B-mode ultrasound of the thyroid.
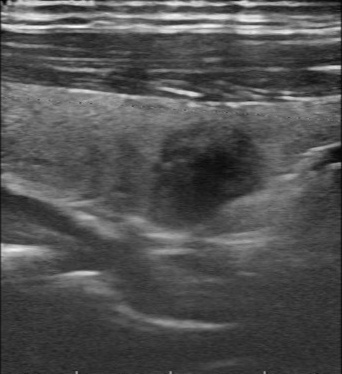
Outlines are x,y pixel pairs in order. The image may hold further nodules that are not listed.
Benign nodule (needle biopsy): [233,121,213,119,181,125,159,147,153,167,155,179,181,215,195,221,210,219,231,198,241,193,255,196,265,172,265,155,247,131].